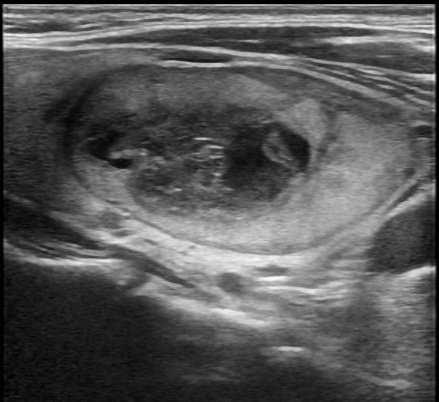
Neck ultrasound showing the thyroid, grey scale.
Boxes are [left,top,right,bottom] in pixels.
A nodule is marked at [67,63,415,249]. Cytology from needle biopsy was benign.